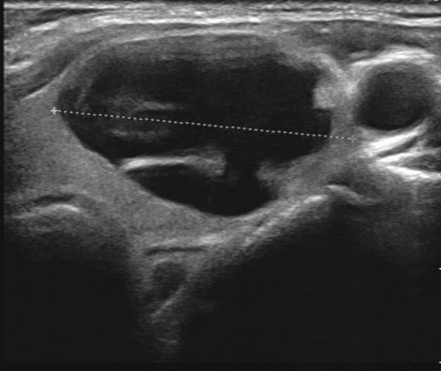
B-mode thyroid ultrasound.
Calipers are visible.
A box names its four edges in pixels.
Location: left=55, top=34, right=353, bottom=221
Cytology: benign